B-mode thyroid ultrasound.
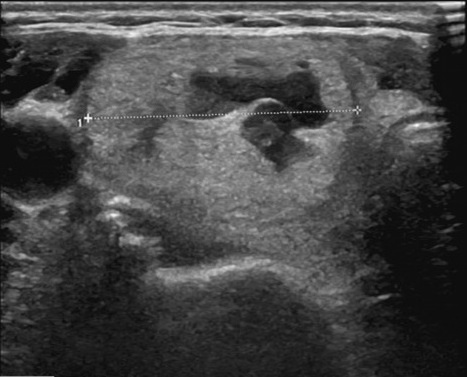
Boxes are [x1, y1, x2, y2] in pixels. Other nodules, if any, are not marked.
{"nodules": [{"box": [86, 36, 354, 224]}], "biopsy": "benign"}